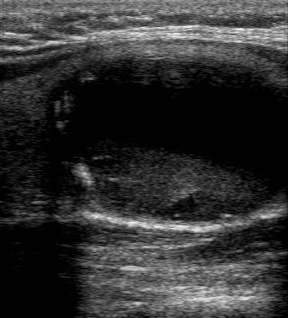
B-mode thyroid ultrasound.
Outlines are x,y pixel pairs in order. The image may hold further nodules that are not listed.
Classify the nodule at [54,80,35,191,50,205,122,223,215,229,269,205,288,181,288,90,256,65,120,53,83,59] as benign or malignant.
Benign.